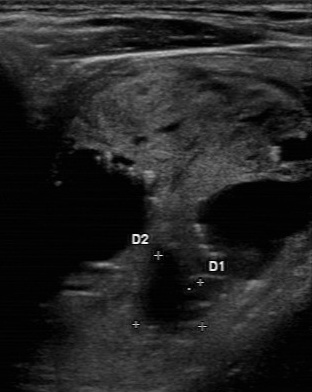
B-mode thyroid ultrasound.
Calipers have been placed.
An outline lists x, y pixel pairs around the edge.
A thyroid nodule, benign on biopsy, at [142, 67, 95, 84, 73, 111, 53, 189, 50, 255, 65, 294, 84, 309, 134, 328, 195, 332, 241, 308, 308, 243, 312, 114, 295, 91, 273, 80, 217, 69].